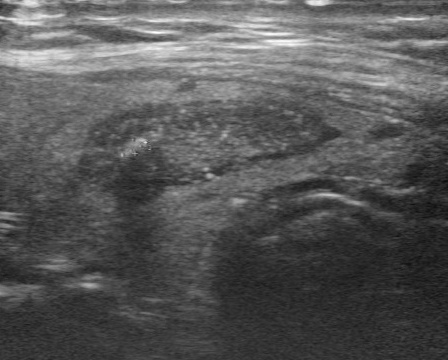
Thyroid sonogram, B-mode.
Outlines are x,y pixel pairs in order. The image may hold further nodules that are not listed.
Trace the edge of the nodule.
[75,164,86,185,110,199,135,201,254,163,316,151,341,132,322,119,319,110,283,99,153,104,94,122,75,151]
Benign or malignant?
Benign.